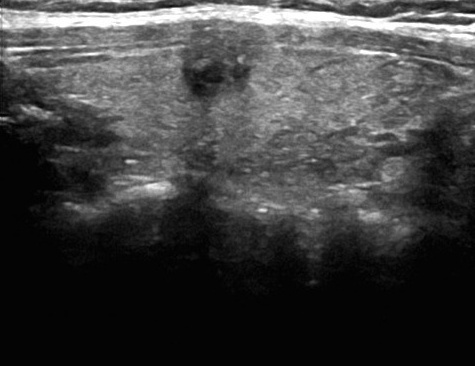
Neck ultrasound showing the thyroid, grey scale.
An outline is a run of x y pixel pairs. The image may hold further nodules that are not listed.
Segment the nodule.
183 49 182 83 185 89 194 96 201 99 234 98 241 96 247 90 250 84 250 73 255 56 253 48 247 45 192 45
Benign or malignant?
Benign.